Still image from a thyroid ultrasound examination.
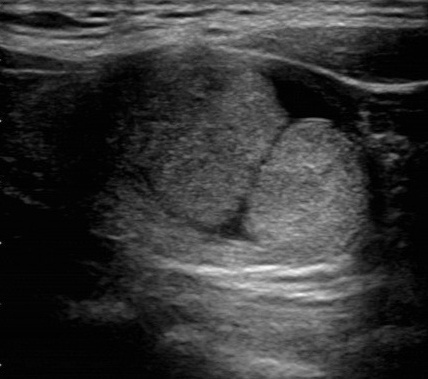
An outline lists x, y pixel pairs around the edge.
A nodule is marked at [209, 71, 179, 110, 151, 166, 152, 184, 164, 208, 191, 227, 277, 257, 338, 259, 360, 235, 370, 185, 363, 155, 333, 121, 282, 110, 264, 78, 241, 69]. Needle biopsy: benign.